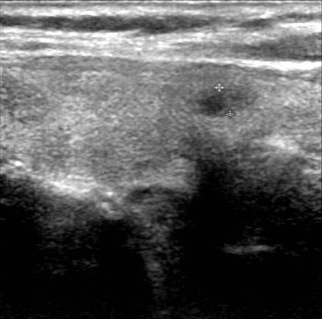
Still image from a thyroid ultrasound examination.
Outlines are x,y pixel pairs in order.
Findings: A nodule is marked at [259,93,255,88,235,83,202,84,181,98,189,112,205,119,219,120,229,118,236,111,249,108,258,99]. Its width is about a quarter of the image's.
Cytology: malignant.